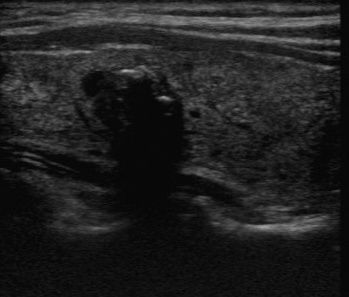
Still image from a thyroid ultrasound examination.
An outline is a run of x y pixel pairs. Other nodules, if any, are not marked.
There is a thyroid nodule at 80 84 83 99 102 133 141 146 169 143 182 136 183 119 174 79 166 71 149 67 107 67 91 71. Biopsy result: benign.